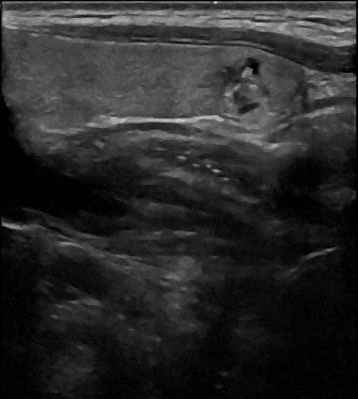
Neck ultrasound showing the thyroid, grey scale.
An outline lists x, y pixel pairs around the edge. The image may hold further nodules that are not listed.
{"nodules": [{"outline": [249, 55, 239, 60, 221, 64, 216, 73, 222, 87, 220, 106, 229, 115, 245, 116, 261, 112, 272, 100, 274, 91, 268, 83, 259, 78, 260, 65, 258, 58]}], "biopsy": "malignant"}